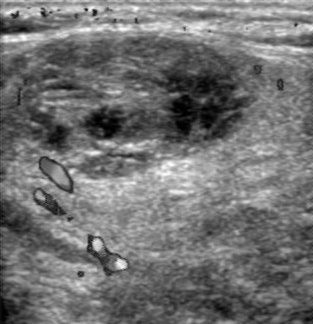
Still image from a thyroid ultrasound examination.
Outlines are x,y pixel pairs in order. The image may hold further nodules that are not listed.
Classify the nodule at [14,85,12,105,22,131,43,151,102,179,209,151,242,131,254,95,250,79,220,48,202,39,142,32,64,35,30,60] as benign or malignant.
It was benign on biopsy.